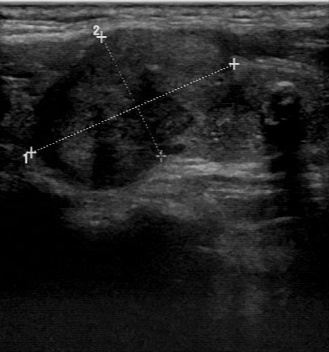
Still image from a thyroid ultrasound examination.
The image carries calipers.
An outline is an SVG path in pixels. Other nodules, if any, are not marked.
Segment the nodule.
M217 40L162 28H119L85 45L34 103L29 146L47 175L79 191H110L134 183L187 150L213 106L226 96L233 78L231 55Z
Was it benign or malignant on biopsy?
Malignant.